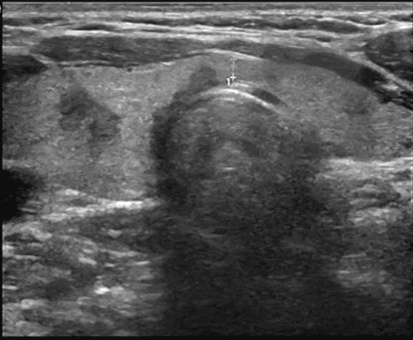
B-mode ultrasound of the thyroid.
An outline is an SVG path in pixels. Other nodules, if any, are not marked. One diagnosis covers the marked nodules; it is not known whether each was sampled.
Finding: There are two marked nodules (left to right): M71 76L55 89V109L58 124L69 130L87 118L90 141L99 150L111 142L120 128L119 111Z; M217 67L208 63L185 75L184 77L189 89L199 91L218 86Z.
Diagnosis on record: malignant, recorded for the image as a whole.